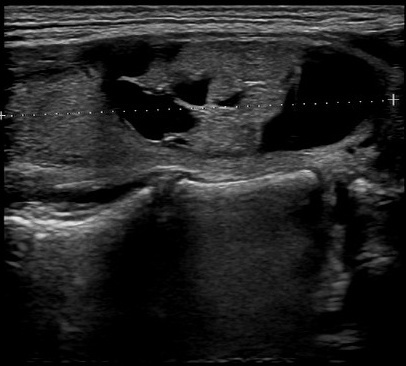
Grey-scale thyroid ultrasound image.
Calipers are visible.
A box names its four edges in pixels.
nodule: left=96, top=41, right=392, bottom=159
biopsy: benign